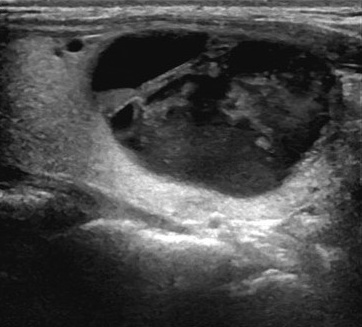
Still image from a thyroid ultrasound examination.
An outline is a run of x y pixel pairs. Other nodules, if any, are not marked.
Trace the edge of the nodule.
84 68 93 103 121 153 158 175 235 199 262 196 305 174 338 138 350 106 337 55 294 38 142 30 109 37
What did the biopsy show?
Benign.